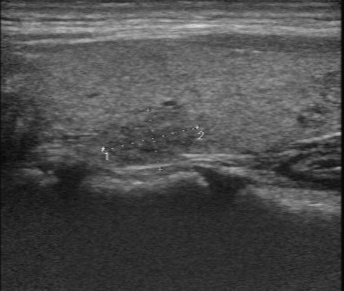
Neck ultrasound showing the thyroid, grey scale.
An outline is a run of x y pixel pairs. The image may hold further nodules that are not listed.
Nodule: 193 124 187 111 173 101 159 100 129 107 109 120 102 130 102 145 112 156 123 161 170 160 182 152 193 140
Biopsy result: benign